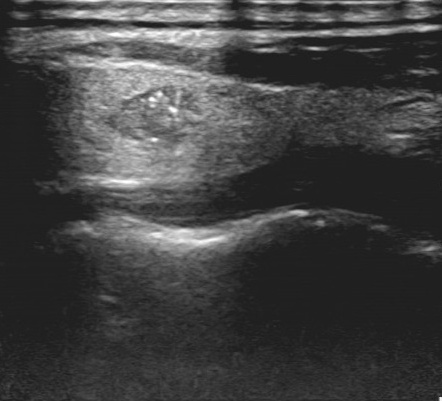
Thyroid sonogram, B-mode.
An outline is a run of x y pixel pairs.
Thyroid nodule: 184 83 169 82 152 86 130 97 120 97 114 108 97 117 107 131 131 141 138 150 146 152 147 166 171 161 203 143 212 132 207 111 198 92. Biopsy result: malignant.